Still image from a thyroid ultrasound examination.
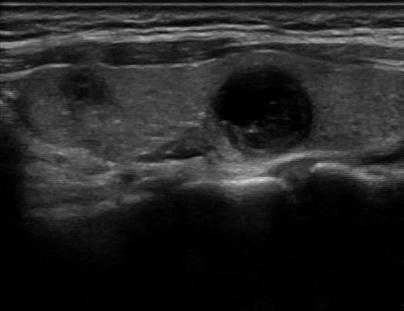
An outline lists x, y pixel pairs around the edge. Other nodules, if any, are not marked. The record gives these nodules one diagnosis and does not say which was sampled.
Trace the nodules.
There are two marked nodules (left to right): [58, 74, 58, 93, 65, 99, 76, 104, 88, 106, 111, 105, 116, 92, 99, 68, 90, 65, 66, 68]; [231, 69, 213, 92, 207, 108, 211, 119, 228, 139, 231, 149, 238, 155, 255, 161, 281, 160, 306, 145, 314, 115, 310, 92, 303, 78, 280, 63, 242, 64].
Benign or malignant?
The diagnosis recorded for this image is benign.